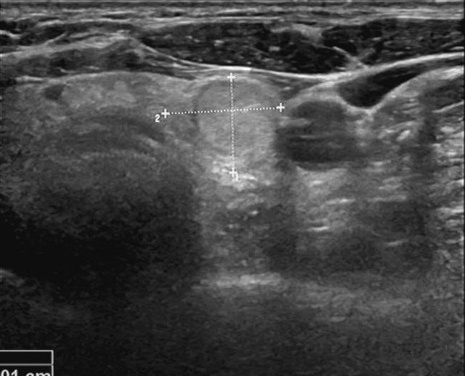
Still image from a thyroid ultrasound examination.
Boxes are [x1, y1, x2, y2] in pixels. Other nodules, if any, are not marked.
{"nodules": [{"box": [192, 77, 277, 155]}], "biopsy": "malignant"}